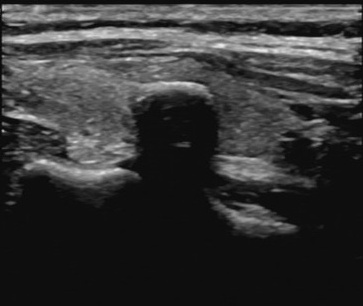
Neck ultrasound showing the thyroid, grey scale.
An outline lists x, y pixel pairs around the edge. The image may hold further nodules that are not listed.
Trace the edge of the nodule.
[139, 87, 131, 102, 130, 124, 144, 148, 183, 157, 223, 154, 220, 98, 215, 78, 170, 78]
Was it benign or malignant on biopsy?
Benign.